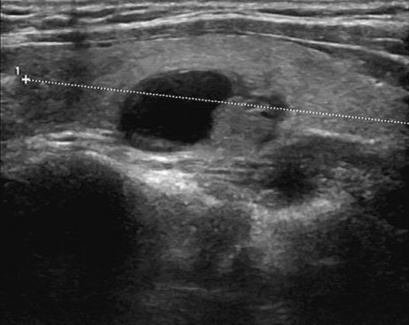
Grey-scale thyroid ultrasound image.
The image carries calipers.
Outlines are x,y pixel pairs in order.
Finding: There is a thyroid nodule at [106,132,122,150,177,154,177,170,189,173,198,191,268,212,298,213,344,192,367,204,381,191,407,192,406,135,296,128,300,93,280,69,166,66,145,73,116,100].
Biopsy outcome: benign.